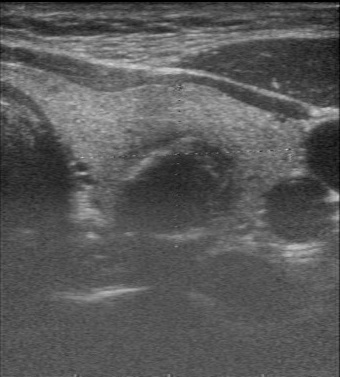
Grey-scale thyroid ultrasound image.
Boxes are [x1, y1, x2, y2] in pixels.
A nodule is marked at [91, 135, 246, 238]. Malignant on needle biopsy.